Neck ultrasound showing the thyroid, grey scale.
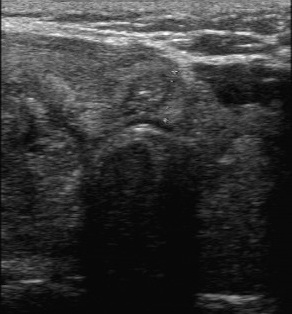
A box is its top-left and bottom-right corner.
A thyroid nodule, benign on biopsy, at (111, 55), (189, 126).